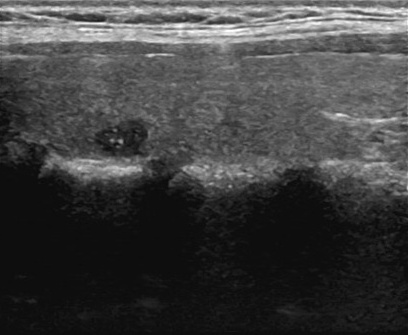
B-mode thyroid ultrasound.
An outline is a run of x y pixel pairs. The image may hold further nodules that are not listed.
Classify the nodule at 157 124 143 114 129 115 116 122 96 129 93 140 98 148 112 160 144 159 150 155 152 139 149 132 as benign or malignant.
Malignant.